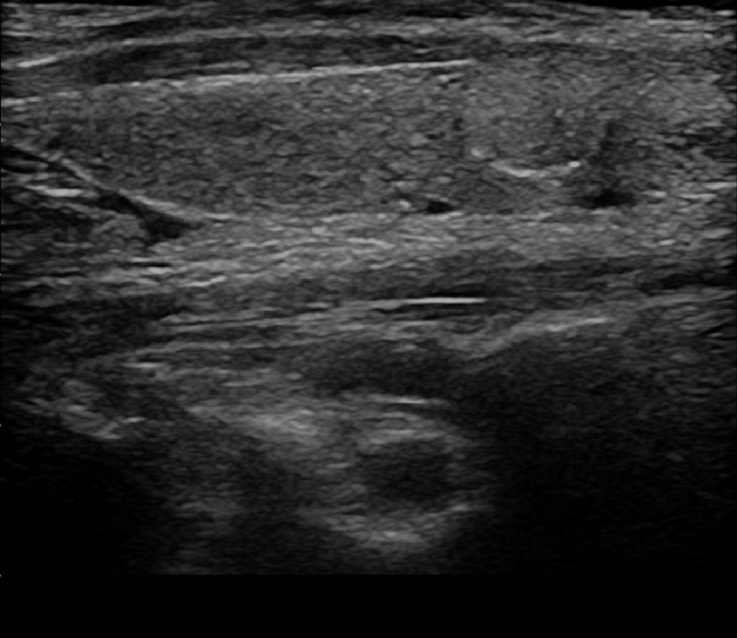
B-mode ultrasound of the thyroid.
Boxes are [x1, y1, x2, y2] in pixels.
A nodule is marked at [464, 64, 599, 174]. Needle biopsy: malignant.